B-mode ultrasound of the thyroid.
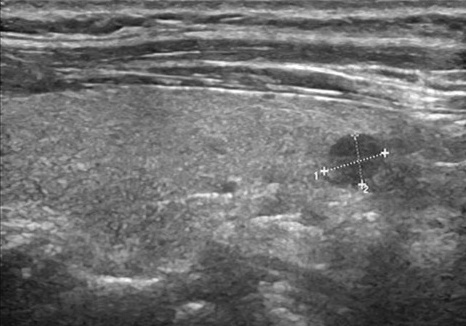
The image carries calipers.
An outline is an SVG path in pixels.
A nodule is marked at M350 131L331 143L322 158L314 165L320 177L328 183L352 193L371 194L380 189L375 181L389 168V148L383 139L366 132Z. Biopsy result: malignant.